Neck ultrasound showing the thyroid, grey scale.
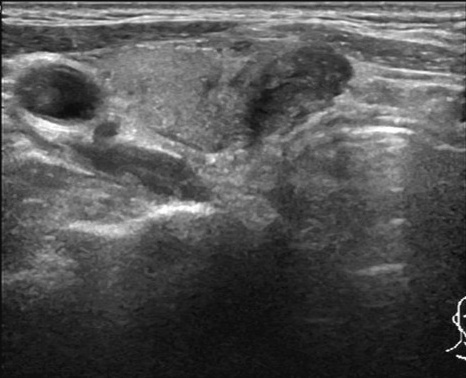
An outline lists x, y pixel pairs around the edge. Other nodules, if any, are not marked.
nodule: [344, 53, 335, 48, 314, 45, 275, 53, 259, 61, 244, 88, 239, 109, 242, 128, 250, 134, 263, 137, 285, 134, 306, 116, 331, 104, 350, 79, 351, 70]
biopsy: malignant